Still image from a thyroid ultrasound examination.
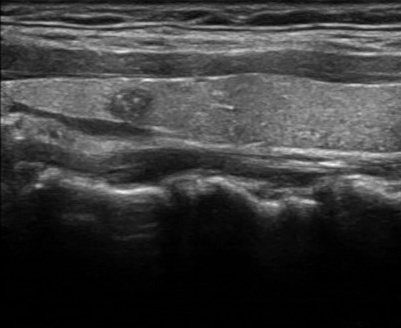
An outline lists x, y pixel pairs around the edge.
Findings: There is a thyroid nodule at [154, 99, 152, 91, 144, 88, 132, 87, 103, 93, 105, 100, 101, 107, 113, 118, 128, 122, 138, 122, 144, 118, 151, 110]. It spans about an eighth of the image width.
Cytology: benign.